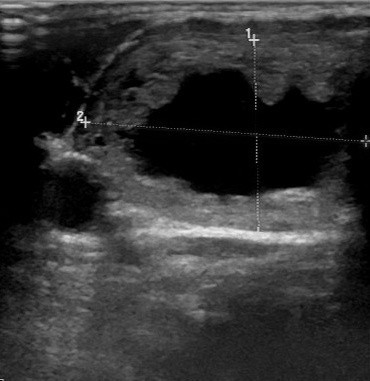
Neck ultrasound showing the thyroid, grey scale.
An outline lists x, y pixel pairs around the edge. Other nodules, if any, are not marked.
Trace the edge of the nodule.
[69, 81, 62, 133, 102, 192, 121, 205, 196, 227, 301, 236, 336, 231, 364, 206, 370, 187, 370, 47, 359, 37, 279, 21, 155, 21, 92, 49]
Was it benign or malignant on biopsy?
Benign.